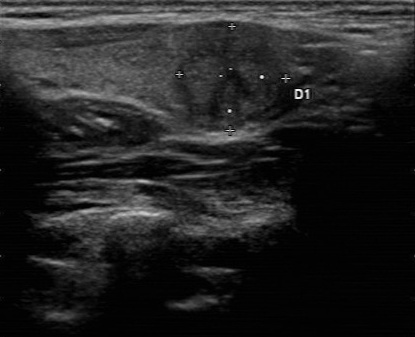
B-mode ultrasound of the thyroid.
Calipers have been placed.
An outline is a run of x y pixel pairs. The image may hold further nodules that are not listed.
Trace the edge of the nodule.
239 23 211 25 195 31 187 39 178 61 179 93 185 111 198 126 218 135 243 134 264 127 281 106 287 85 287 68 277 45 265 33
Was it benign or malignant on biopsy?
Malignant.